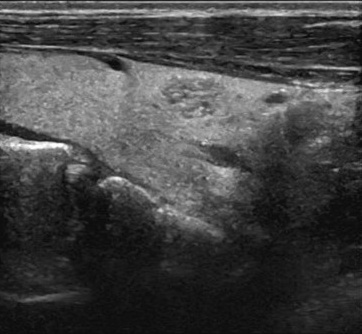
Neck ultrasound showing the thyroid, grey scale.
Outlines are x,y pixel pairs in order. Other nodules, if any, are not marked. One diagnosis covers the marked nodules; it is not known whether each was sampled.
There are two marked nodules (left to right): [160,82,159,88,164,103,169,105,184,119,199,125,228,126,232,125,238,118,235,95,227,86,220,83,214,77,174,73]; [290,94,287,88,281,86,268,92,263,101,281,105,287,101]. One diagnosis is recorded for this image: benign.